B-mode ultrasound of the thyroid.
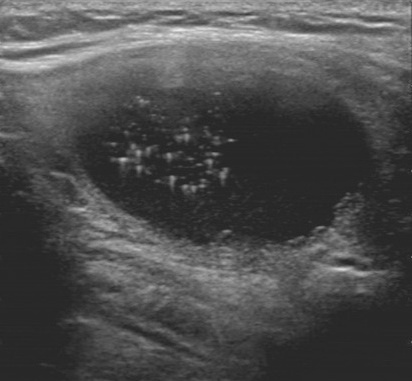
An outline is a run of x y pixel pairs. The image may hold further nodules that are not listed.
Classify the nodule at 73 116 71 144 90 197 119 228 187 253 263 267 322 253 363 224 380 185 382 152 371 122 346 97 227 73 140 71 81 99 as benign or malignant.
Biopsy result: benign.